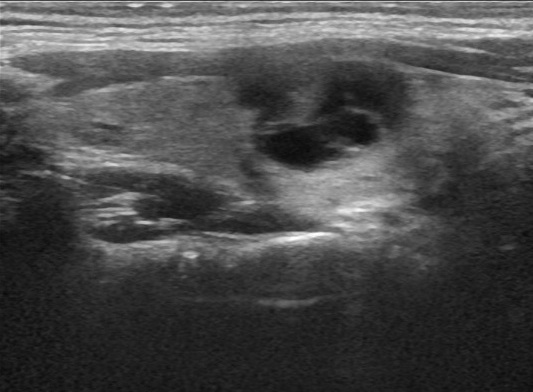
B-mode thyroid ultrasound.
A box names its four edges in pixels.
Benign nodule (needle biopsy): left=230, top=57, right=410, bottom=171.